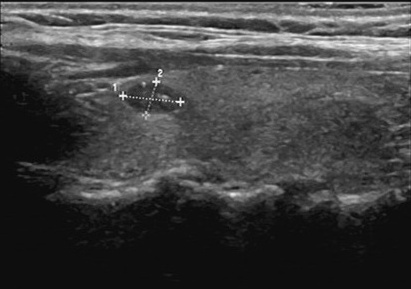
B-mode thyroid ultrasound.
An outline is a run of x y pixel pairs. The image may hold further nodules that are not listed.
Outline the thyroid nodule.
123 93 123 96 128 108 145 116 153 118 164 118 179 112 183 107 184 97 177 91 168 86 156 82 142 83 126 87
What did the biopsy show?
Benign.